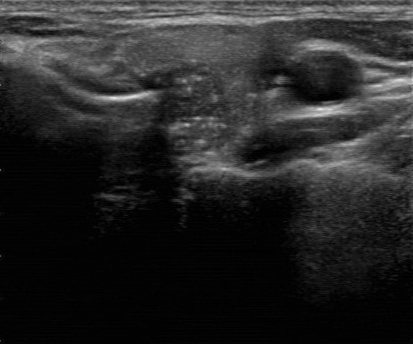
Thyroid sonogram, B-mode.
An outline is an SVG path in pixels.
Findings: A focal thyroid nodule is seen at M222 63L205 60L181 62L151 72L143 79V88L166 91L160 111L159 132L166 150L171 154L183 157L212 154L226 147L235 136L229 75Z.
Cytology: malignant.